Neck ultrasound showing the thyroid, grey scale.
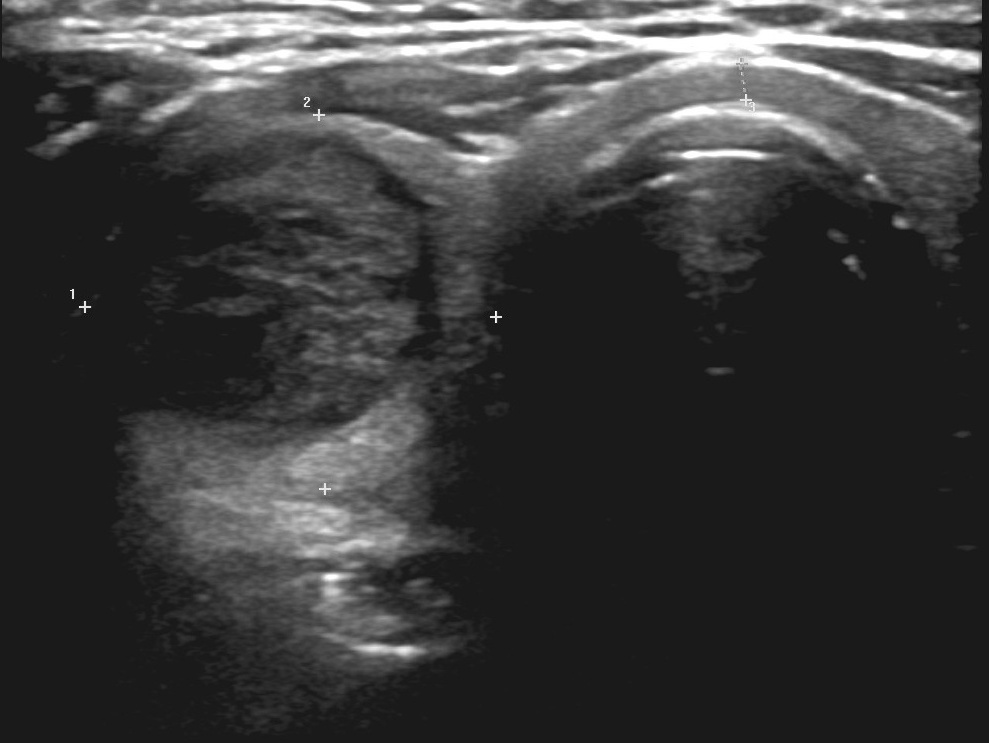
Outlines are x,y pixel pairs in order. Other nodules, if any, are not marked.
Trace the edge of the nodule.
[329,131,192,139,106,220,81,277,81,308,108,384,149,424,222,449,273,449,381,415,407,398,438,353,455,304,449,233,401,169]
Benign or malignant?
Malignant.